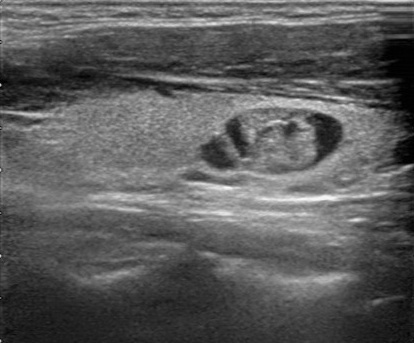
Thyroid sonogram, B-mode.
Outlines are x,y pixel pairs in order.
nodule: [344,121,328,110,309,105,271,104,241,109,227,119,220,133,199,145,199,159,212,170,225,174,283,174,315,169,336,155,345,136]
biopsy: benign